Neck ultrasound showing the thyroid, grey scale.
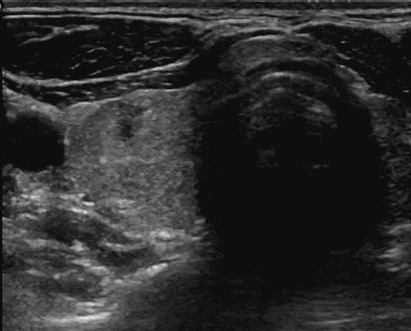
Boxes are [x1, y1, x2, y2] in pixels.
Ultrasound: Thyroid nodule: [96, 99, 154, 147]. Its width is about an eighth of the image's.
Biopsy: malignant.